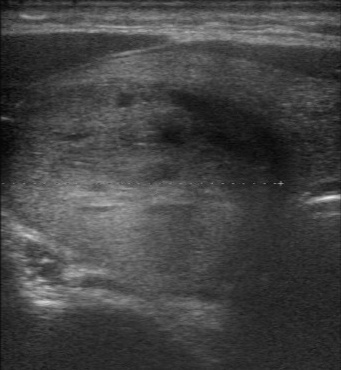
Neck ultrasound showing the thyroid, grey scale.
Calipers have been placed.
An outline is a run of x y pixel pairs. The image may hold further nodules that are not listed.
Biopsy-proven benign nodule at 10 112 0 155 7 209 39 234 103 263 206 268 244 255 270 222 278 175 268 152 231 109 203 92 162 80 84 79 31 92.